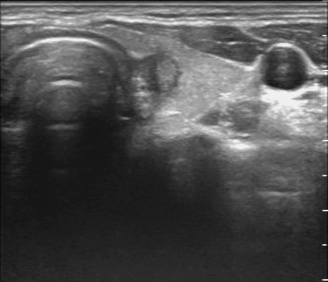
B-mode ultrasound of the thyroid.
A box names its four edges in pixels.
There is a thyroid nodule at left=126, top=51, right=180, bottom=123. Its width is about a sixth of the image's. Biopsy result: malignant.